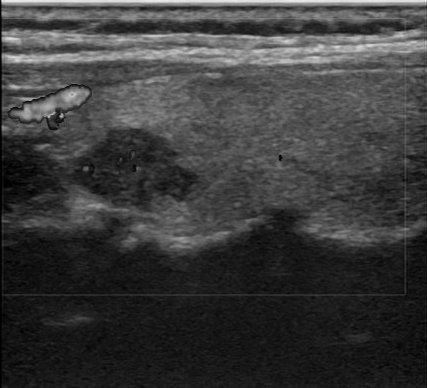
Still image from a thyroid ultrasound examination.
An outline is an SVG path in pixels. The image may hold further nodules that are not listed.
A nodule is marked at M72 155V174L77 184L91 195L109 203H126L158 212L169 211L195 192L201 181L199 175L185 166L169 144L154 133L119 129L103 134L93 146Z. It spans about a third of the image width. Malignant on needle biopsy.